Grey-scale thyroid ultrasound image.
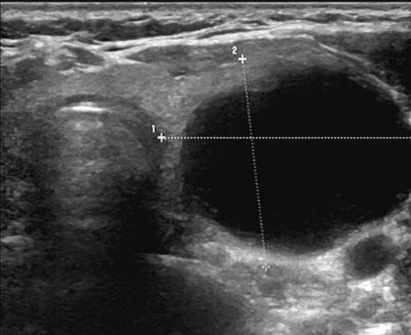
The image carries calipers.
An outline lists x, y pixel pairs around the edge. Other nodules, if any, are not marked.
A nodule is marked at [279, 55, 245, 83, 205, 95, 177, 133, 170, 210, 204, 220, 252, 250, 303, 263, 401, 214, 411, 195, 411, 125, 369, 74, 315, 57]. Its width is about three fifths of the image's. Cytology from needle biopsy was benign.